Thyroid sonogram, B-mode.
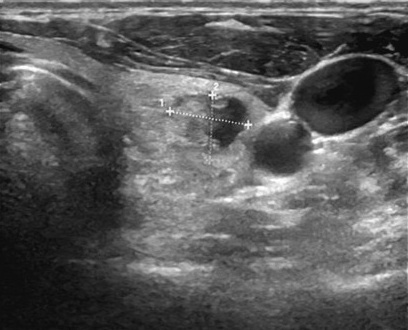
The image carries calipers.
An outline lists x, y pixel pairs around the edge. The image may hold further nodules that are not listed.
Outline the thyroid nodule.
[180, 91, 172, 95, 168, 105, 168, 115, 185, 134, 193, 156, 199, 161, 210, 162, 222, 154, 229, 142, 237, 138, 248, 124, 247, 108, 234, 97, 195, 91]
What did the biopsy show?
Cytology from needle biopsy was benign.